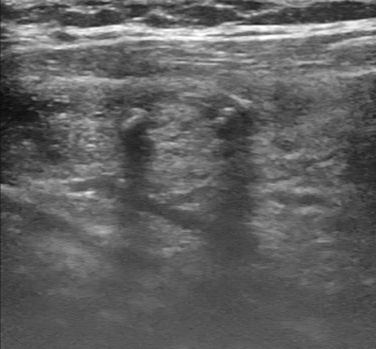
Still image from a thyroid ultrasound examination.
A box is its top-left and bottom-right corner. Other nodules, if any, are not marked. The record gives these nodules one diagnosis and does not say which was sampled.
Findings: Two nodules are marked, from left to right: (115, 104), (153, 138); (204, 89), (254, 129).
Recorded diagnosis: benign, recorded for the image as a whole.